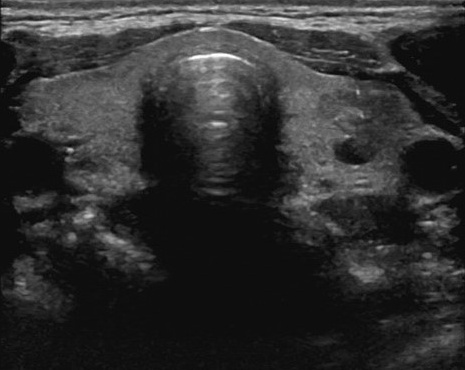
Neck ultrasound showing the thyroid, grey scale.
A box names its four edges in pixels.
A thyroid nodule, benign on biopsy, at left=317, top=87, right=417, bottom=166.